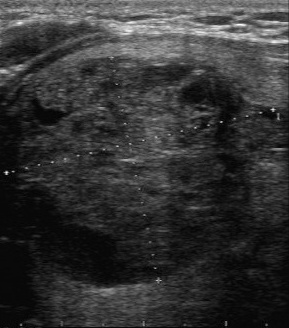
Grey-scale thyroid ultrasound image.
The image carries calipers.
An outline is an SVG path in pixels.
nodule: M289 99L281 105L245 98L242 75L198 52L65 56L29 77L3 110L1 179L42 275L60 288L108 290L193 278L221 266L248 268L263 241L261 167L288 163Z
biopsy: malignant